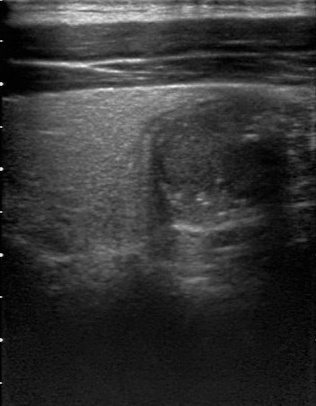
Still image from a thyroid ultrasound examination.
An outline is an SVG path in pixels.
Findings: A focal thyroid nodule is seen at M139 125L137 197L153 226L177 223L206 231L313 215L315 112L297 98L259 88H201L162 99Z.
Cytology: malignant.